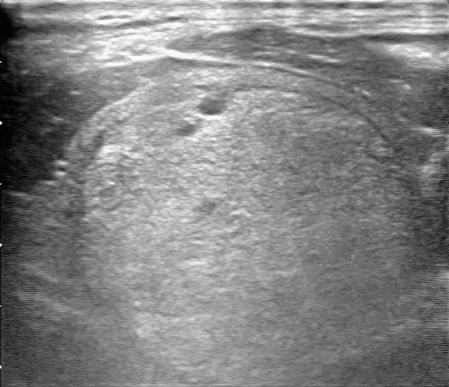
Grey-scale thyroid ultrasound image.
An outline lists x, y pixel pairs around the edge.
Location: [355, 104, 299, 83, 237, 82, 162, 96, 98, 126, 66, 186, 72, 290, 118, 359, 190, 386, 284, 386, 395, 342, 429, 276, 424, 191, 396, 136]
Cytology: benign